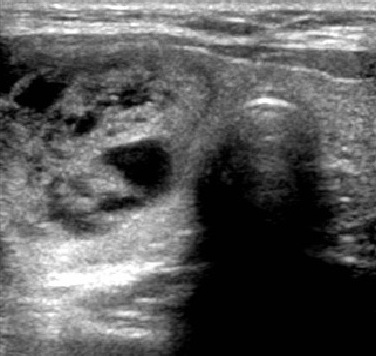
Thyroid sonogram, B-mode.
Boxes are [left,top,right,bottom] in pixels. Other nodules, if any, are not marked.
A nodule is marked at [0,32,216,244]. Biopsy result: benign.